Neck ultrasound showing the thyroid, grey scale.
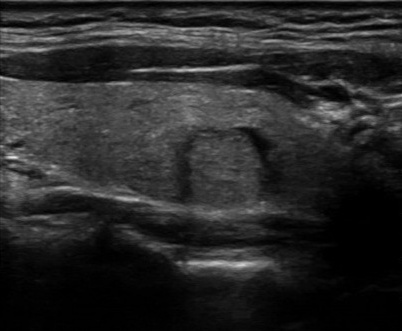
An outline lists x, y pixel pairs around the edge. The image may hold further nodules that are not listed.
{"nodules": [{"outline": [184, 132, 175, 163, 178, 199, 184, 205, 196, 204, 206, 211, 255, 207, 277, 195, 283, 173, 276, 163, 268, 159, 277, 146, 268, 138, 264, 127, 218, 127, 208, 124, 194, 126]}], "biopsy": "benign"}